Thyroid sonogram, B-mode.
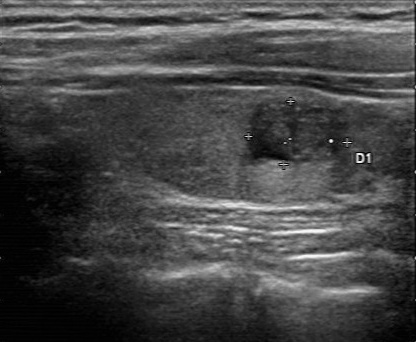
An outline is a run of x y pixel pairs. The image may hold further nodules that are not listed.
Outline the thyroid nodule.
253 105 239 161 255 165 271 161 323 165 332 164 342 158 350 137 347 106 326 100 290 102 270 97
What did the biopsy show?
It was malignant on biopsy.